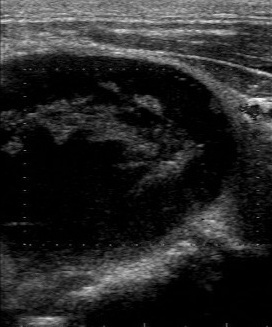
Still image from a thyroid ultrasound examination.
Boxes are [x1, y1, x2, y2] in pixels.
A thyroid nodule, benign on biopsy, at [0, 46, 240, 278].